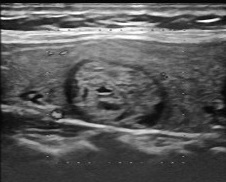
Neck ultrasound showing the thyroid, grey scale.
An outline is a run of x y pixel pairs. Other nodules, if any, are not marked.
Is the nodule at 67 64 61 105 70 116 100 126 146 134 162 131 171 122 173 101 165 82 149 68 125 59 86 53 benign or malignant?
Biopsy result: malignant.